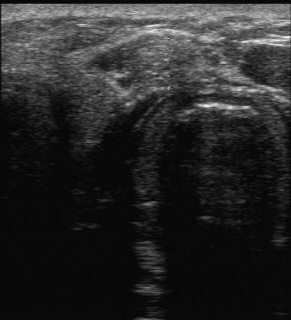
Thyroid sonogram, B-mode.
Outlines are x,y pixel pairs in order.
Thyroid nodule: [196,64,188,53,169,37,146,37,126,41,88,61,90,68,99,74,109,75,114,87,129,97,129,101,140,101,156,93,163,93,186,85,190,82]. It spans about two fifths of the image width. Benign on needle biopsy.